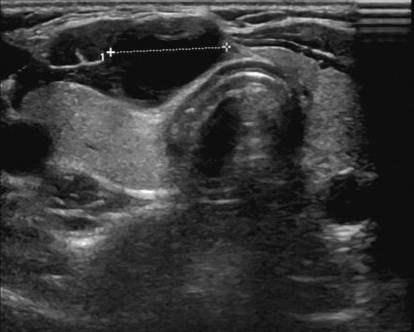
B-mode ultrasound of the thyroid.
Calipers have been placed.
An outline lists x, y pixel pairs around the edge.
A focal thyroid nodule is seen at [226, 28, 215, 21, 191, 31, 141, 34, 120, 31, 106, 48, 105, 73, 112, 87, 129, 105, 138, 109, 152, 109, 220, 67, 237, 52]. It spans about a third of the image width. Cytology from needle biopsy was malignant.